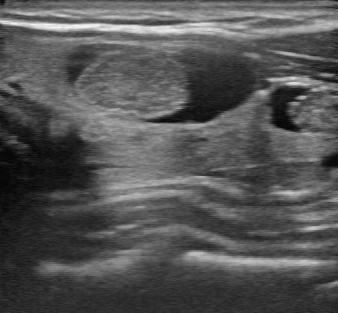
Thyroid sonogram, B-mode.
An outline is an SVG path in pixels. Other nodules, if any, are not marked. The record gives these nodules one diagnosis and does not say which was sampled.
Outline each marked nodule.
There are two marked nodules (left to right): M61 47L62 78L79 98L110 114L145 123L221 116L245 104L258 74L259 60L224 47L120 44L82 37Z; M338 90L331 82L321 77L287 80L278 84L259 102L267 123L287 133L311 137L336 136Z.
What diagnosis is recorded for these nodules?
The diagnosis recorded for this image is benign.